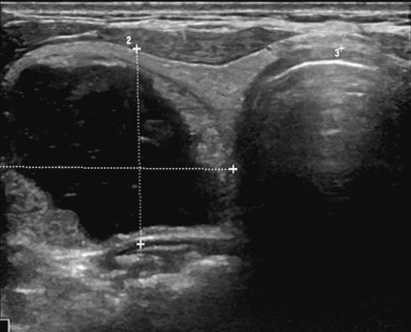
Grey-scale thyroid ultrasound image.
Calipers are visible.
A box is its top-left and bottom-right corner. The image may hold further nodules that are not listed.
Location: (0, 51), (229, 250)
Cytology: benign